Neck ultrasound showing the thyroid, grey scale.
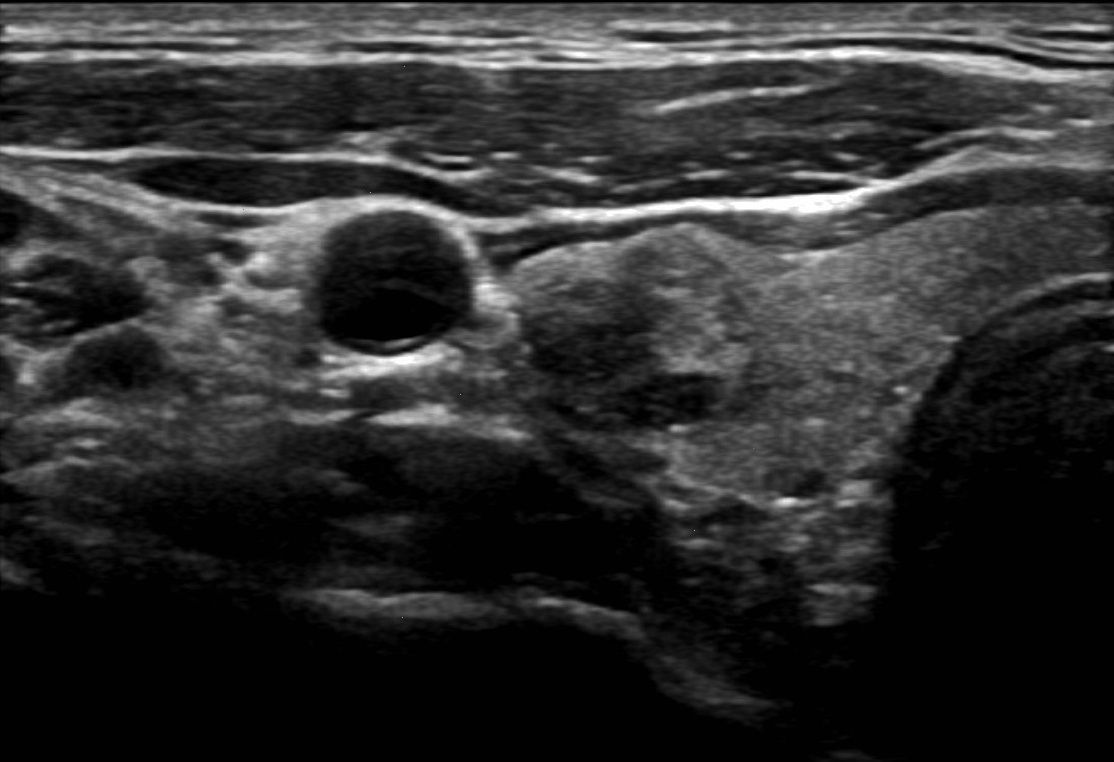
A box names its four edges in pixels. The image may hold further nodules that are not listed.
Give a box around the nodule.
left=493, top=230, right=808, bottom=436
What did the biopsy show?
Benign.